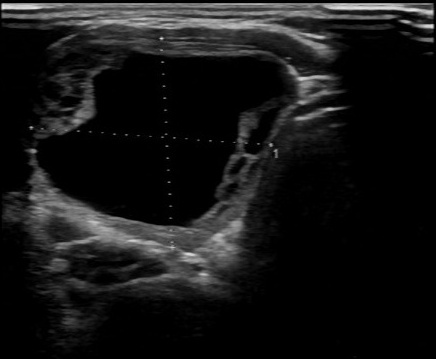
Thyroid sonogram, B-mode.
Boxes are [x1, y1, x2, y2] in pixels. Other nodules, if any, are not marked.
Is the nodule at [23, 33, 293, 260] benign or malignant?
Benign.